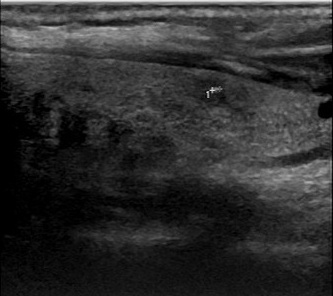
B-mode thyroid ultrasound.
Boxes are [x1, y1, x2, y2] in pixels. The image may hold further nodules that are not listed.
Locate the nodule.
[204, 82, 226, 104]
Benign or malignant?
Recorded diagnosis: benign.